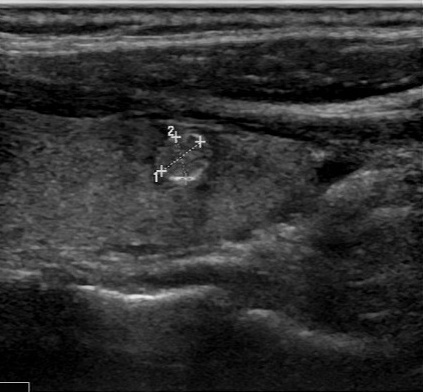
B-mode ultrasound of the thyroid.
Calipers have been placed.
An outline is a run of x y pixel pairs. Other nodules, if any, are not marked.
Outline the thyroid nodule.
112 127 108 153 140 170 158 185 173 191 188 193 207 182 212 169 212 143 204 130 195 125 159 124 142 117 123 118
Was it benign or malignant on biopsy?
Malignant.